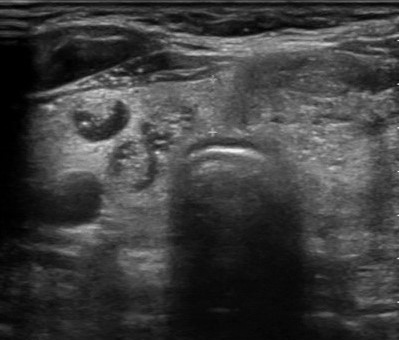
Neck ultrasound showing the thyroid, grey scale.
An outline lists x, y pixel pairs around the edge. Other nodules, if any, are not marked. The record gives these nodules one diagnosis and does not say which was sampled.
Two areas are marked as nodules, from left to right: [126, 100, 117, 96, 102, 96, 89, 99, 80, 99, 73, 110, 73, 127, 76, 135, 79, 136, 81, 139, 91, 143, 105, 142, 114, 137, 128, 121, 128, 110, 130, 105]; [189, 105, 175, 99, 161, 100, 142, 111, 136, 134, 115, 144, 102, 164, 102, 175, 107, 185, 134, 195, 150, 187, 154, 177, 155, 159, 174, 152, 192, 128, 192, 111] (lobed; may hold touching nodules). One diagnosis is recorded for this image: benign.